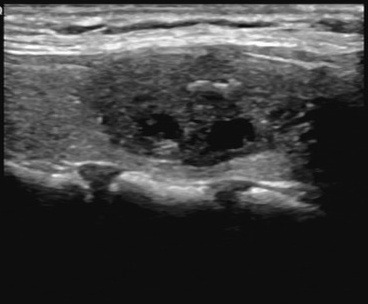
Grey-scale thyroid ultrasound image.
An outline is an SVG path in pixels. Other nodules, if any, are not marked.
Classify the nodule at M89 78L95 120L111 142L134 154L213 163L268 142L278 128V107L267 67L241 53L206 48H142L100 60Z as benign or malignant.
Benign.